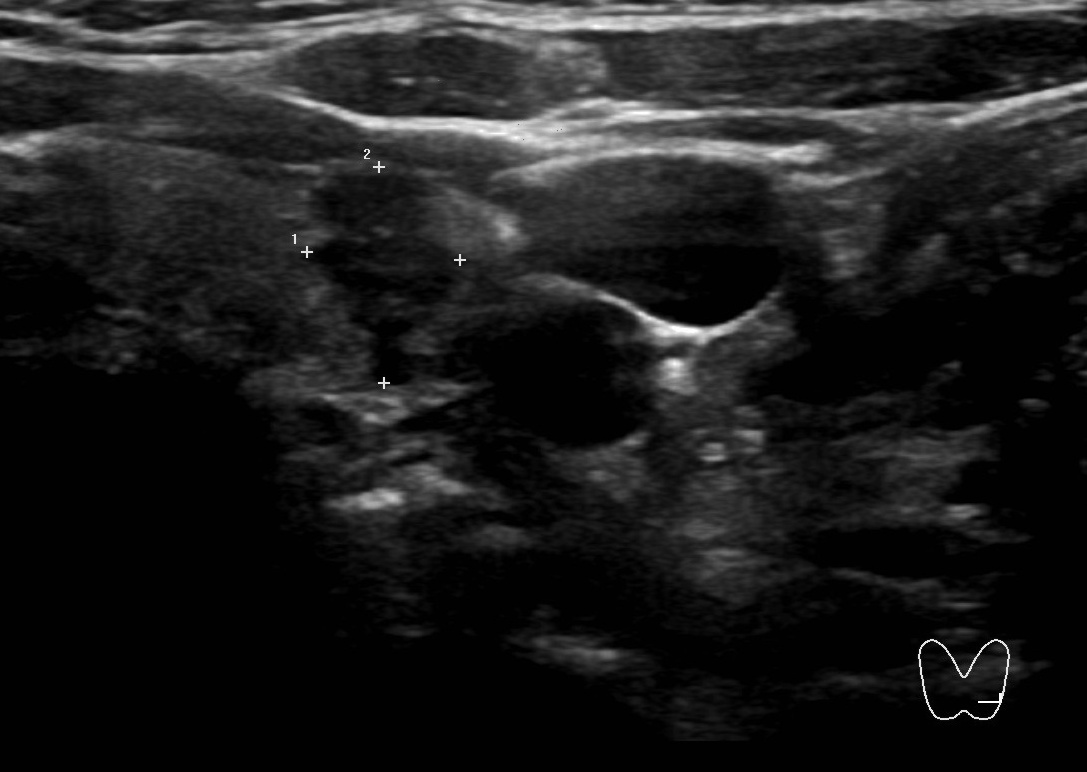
Still image from a thyroid ultrasound examination.
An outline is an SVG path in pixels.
Location: M343 171L315 188L307 214L305 277L314 329L339 360L367 381L398 382L421 366L451 322L464 265L458 233L433 189L410 173L374 166Z
Cytology: malignant